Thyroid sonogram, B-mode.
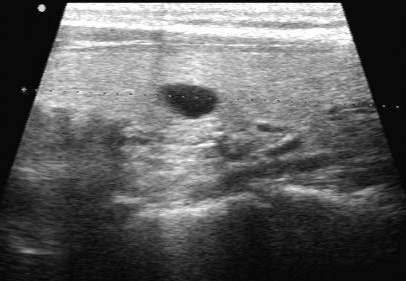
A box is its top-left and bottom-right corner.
A thyroid nodule, benign on biopsy, at (153, 81), (217, 117).